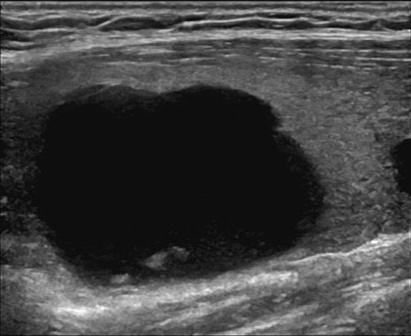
B-mode thyroid ultrasound.
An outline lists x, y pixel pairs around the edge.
There is a thyroid nodule at [314, 159, 266, 101, 219, 83, 95, 85, 39, 95, 18, 113, 17, 164, 27, 209, 58, 257, 90, 285, 211, 279, 313, 242, 326, 217, 326, 190]. Benign on needle biopsy.